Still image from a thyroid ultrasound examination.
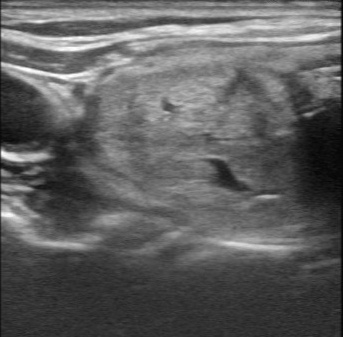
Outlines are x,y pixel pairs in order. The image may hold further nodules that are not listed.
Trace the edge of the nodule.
[98,81,87,106,87,131,112,175,133,192,164,202,250,208,284,204,302,185,305,135,295,88,252,52,228,45,157,46,121,61]
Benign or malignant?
It was benign on biopsy.